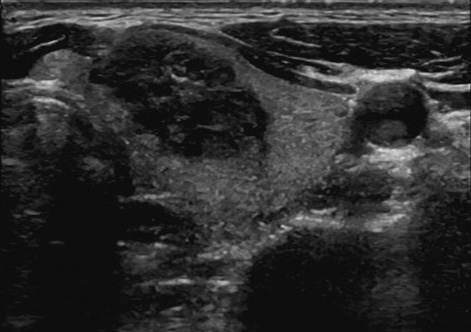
Thyroid sonogram, B-mode.
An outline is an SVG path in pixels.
Thyroid nodule: M88 68L87 83L103 85V96L128 114L139 134L151 136L163 156L197 165L220 160L262 161L269 152V134L277 120L252 85L241 79L230 56H218L186 37L149 31L136 33L107 49Z. Its width is about two fifths of the image's. Malignant on needle biopsy.